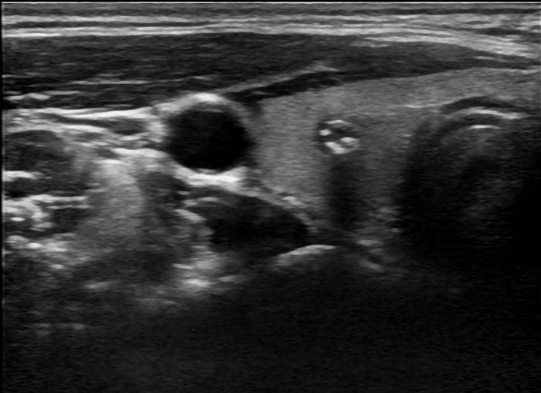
B-mode thyroid ultrasound.
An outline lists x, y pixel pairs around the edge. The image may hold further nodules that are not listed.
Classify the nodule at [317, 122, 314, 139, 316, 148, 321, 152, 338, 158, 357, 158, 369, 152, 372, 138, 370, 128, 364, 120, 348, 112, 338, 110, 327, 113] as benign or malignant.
Malignant.